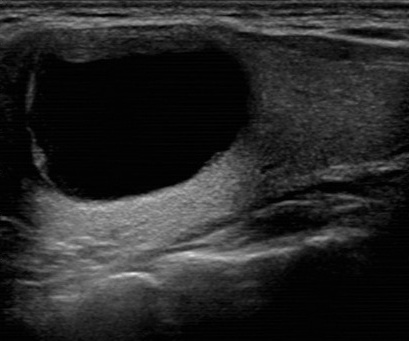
Thyroid sonogram, B-mode.
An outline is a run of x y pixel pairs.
Benign nodule (needle biopsy): 252 73 208 40 191 50 105 54 78 62 53 51 40 54 25 87 31 161 46 184 75 202 115 203 172 189 217 162 248 133. Its width is about three fifths of the image's.